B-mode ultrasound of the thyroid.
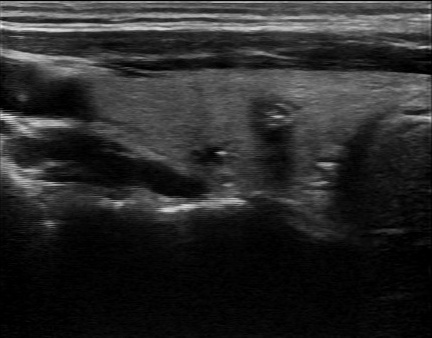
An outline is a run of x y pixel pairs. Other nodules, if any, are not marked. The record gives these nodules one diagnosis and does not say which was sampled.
Two nodules are marked, from left to right: 188 148 189 161 195 165 206 168 233 168 240 162 241 151 238 144 232 139 212 138 197 142 189 146; 247 107 247 117 251 123 257 127 276 131 281 131 293 127 301 110 298 104 291 99 282 95 264 93 255 96. One diagnosis is recorded for this image: malignant.